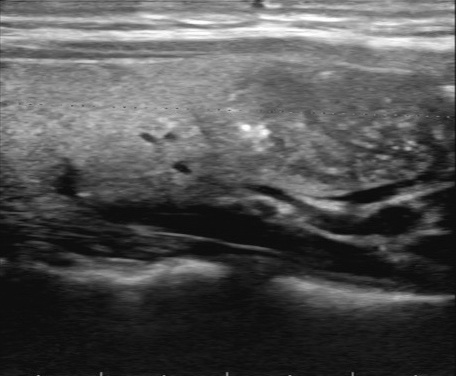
Thyroid sonogram, B-mode.
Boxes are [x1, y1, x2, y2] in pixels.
Findings: A nodule is marked at [94, 61, 456, 258]. Its width is about three quarters of the image's.
Cytology: malignant.